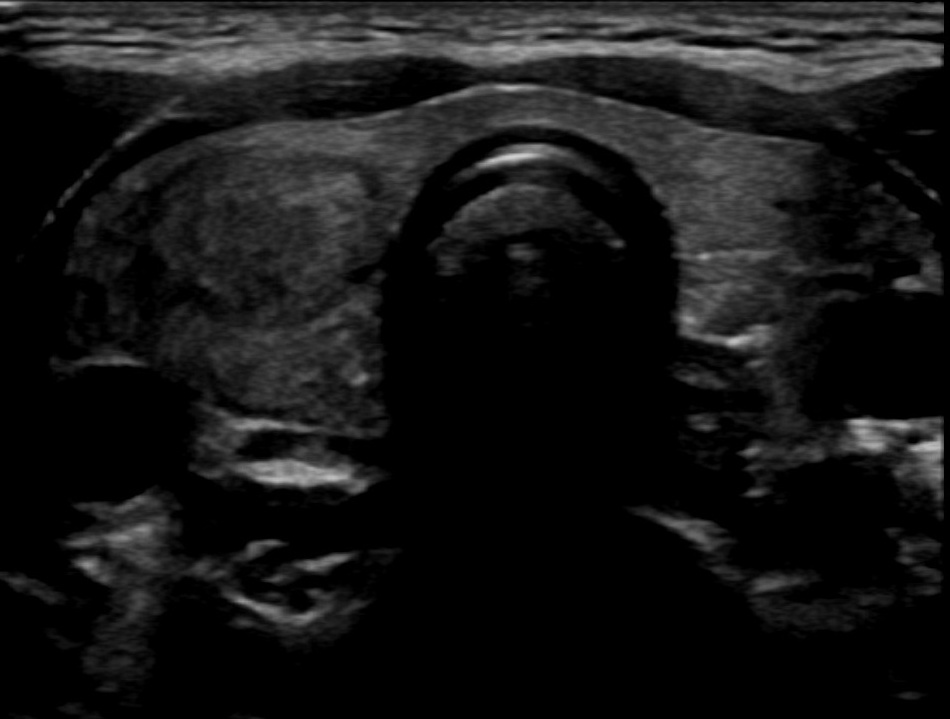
Neck ultrasound showing the thyroid, grey scale.
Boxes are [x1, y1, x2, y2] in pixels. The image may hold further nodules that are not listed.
{"nodules": [{"box": [90, 140, 391, 336]}], "biopsy": "benign"}